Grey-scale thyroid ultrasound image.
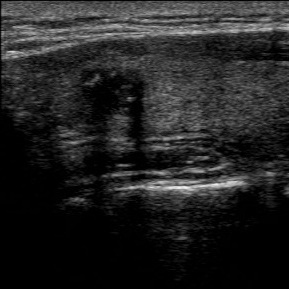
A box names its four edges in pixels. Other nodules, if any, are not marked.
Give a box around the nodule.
left=78, top=63, right=146, bottom=119
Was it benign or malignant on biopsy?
Malignant.